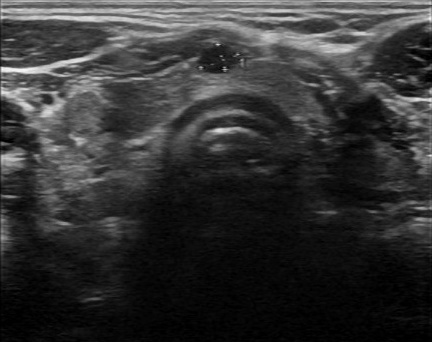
Neck ultrasound showing the thyroid, grey scale.
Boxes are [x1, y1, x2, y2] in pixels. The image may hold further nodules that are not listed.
{"nodules": [{"box": [198, 42, 245, 75]}], "recorded_diagnosis": "malignant"}